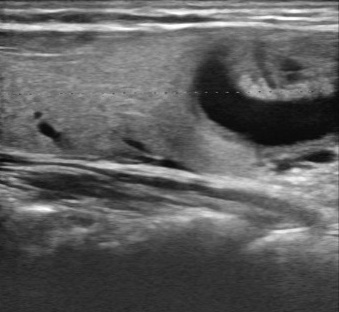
Thyroid sonogram, B-mode.
Calipers have been placed.
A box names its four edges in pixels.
A focal thyroid nodule is seen at left=196, top=41, right=339, bottom=143. Its width is about two fifths of the image's. Biopsy result: benign.